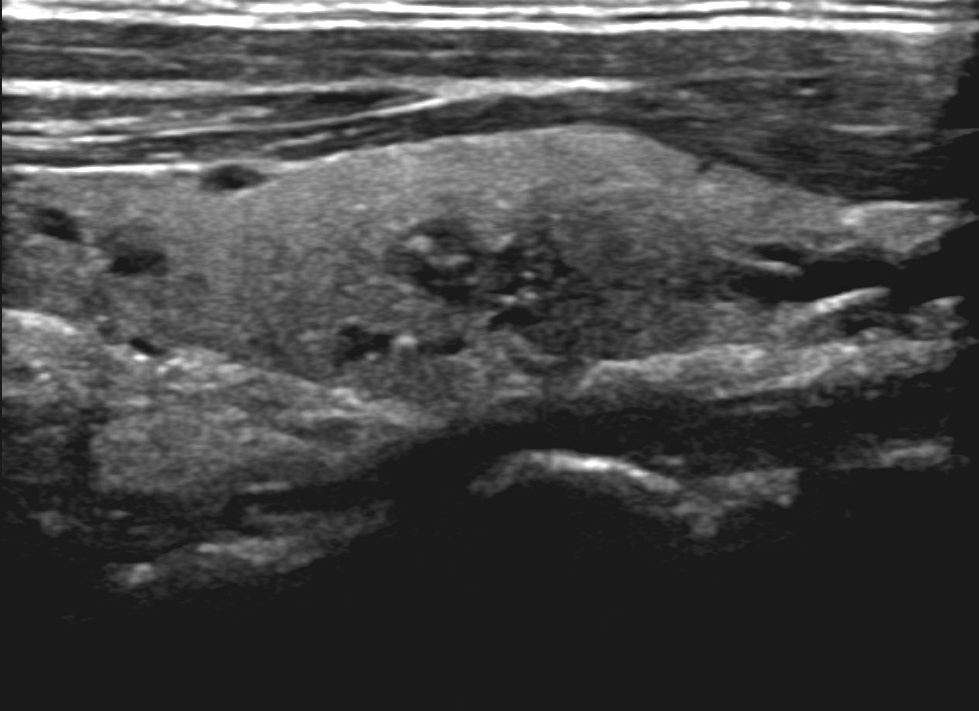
Grey-scale thyroid ultrasound image.
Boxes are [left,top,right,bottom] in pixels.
A thyroid nodule, malignant on biopsy, at [368,192,718,358].